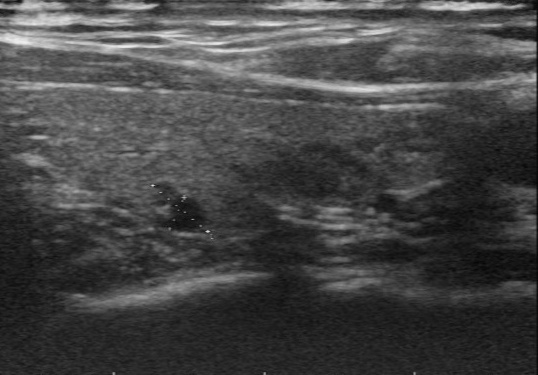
B-mode ultrasound of the thyroid.
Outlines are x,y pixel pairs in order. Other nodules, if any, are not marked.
Findings: A nodule is marked at [150,181,145,196,147,217,158,230,177,237,213,237,212,224,207,213,207,203,193,183,172,178,156,178]. Its width is about an eighth of the image's.
Cytology: malignant.